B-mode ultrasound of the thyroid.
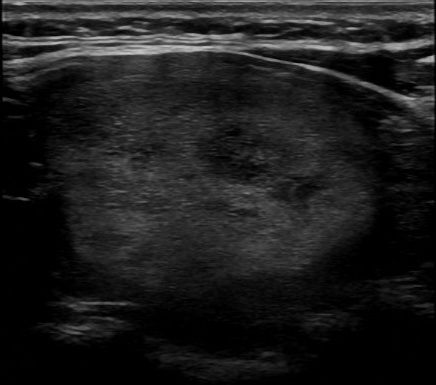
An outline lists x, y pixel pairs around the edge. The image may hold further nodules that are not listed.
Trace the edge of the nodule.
[23, 99, 14, 178, 26, 227, 70, 288, 177, 308, 271, 303, 357, 254, 386, 222, 398, 186, 375, 103, 344, 81, 196, 55, 109, 56, 56, 68]
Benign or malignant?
Needle biopsy: benign.